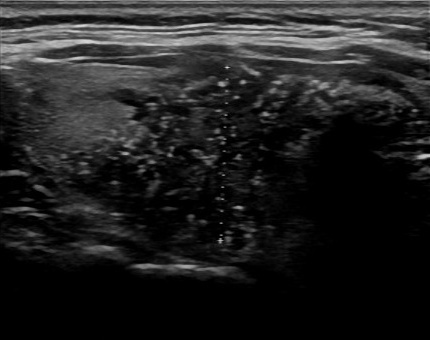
Still image from a thyroid ultrasound examination.
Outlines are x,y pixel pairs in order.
A focal thyroid nodule is seen at [32,152,52,181,97,204,142,252,210,268,240,260,251,247,405,222,430,200,430,123,413,101,357,80,281,77,230,63,182,82,102,86,130,121,86,147]. Biopsy result: malignant.